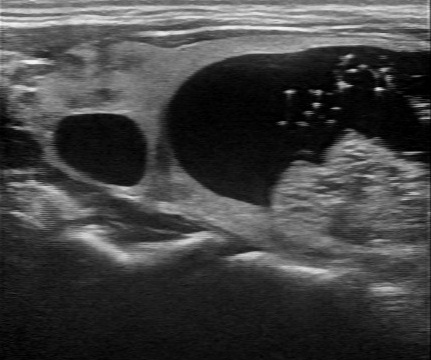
B-mode ultrasound of the thyroid.
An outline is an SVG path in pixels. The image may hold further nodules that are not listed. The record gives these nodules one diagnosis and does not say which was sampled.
Two nodules are marked, from left to right: M54 123L51 135L52 150L64 166L93 181L131 189L142 183L150 167L148 135L126 113L80 111L69 113Z; M182 80L156 116L181 167L209 190L265 210L274 248L398 284L415 278L431 258V51L346 42L216 59Z. The diagnosis recorded for this image is benign.